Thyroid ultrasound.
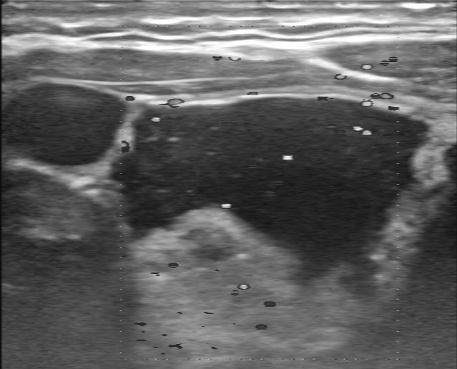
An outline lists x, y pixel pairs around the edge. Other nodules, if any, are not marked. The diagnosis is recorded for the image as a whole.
{"nodules": [{"outline": [133, 103, 104, 176, 125, 240, 215, 212, 274, 247, 296, 284, 372, 305, 398, 291, 447, 184, 447, 133, 427, 111, 345, 89]}], "recorded_diagnosis": "benign"}